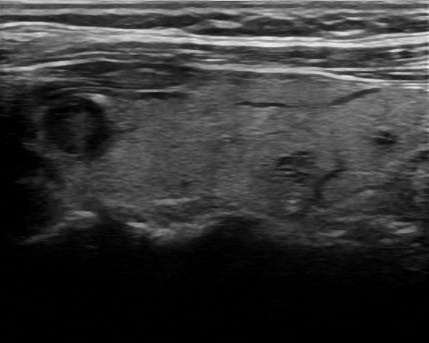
Neck ultrasound showing the thyroid, grey scale.
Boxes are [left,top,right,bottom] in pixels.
A nodule is marked at [41,92,116,158]. It was malignant on biopsy.